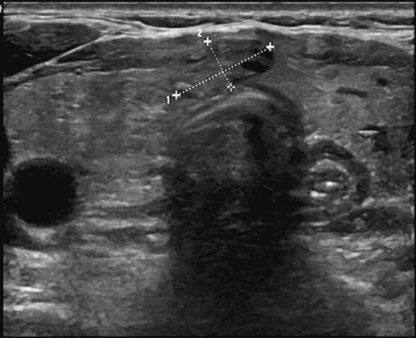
B-mode thyroid ultrasound.
Calipers have been placed.
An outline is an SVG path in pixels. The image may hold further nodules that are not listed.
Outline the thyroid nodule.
M263 37L236 29L212 30L194 37L181 47L168 79L174 95L184 104H203L255 86L267 76L270 66L269 47Z
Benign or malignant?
Benign.